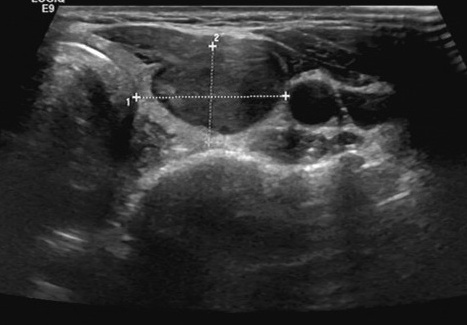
B-mode ultrasound of the thyroid.
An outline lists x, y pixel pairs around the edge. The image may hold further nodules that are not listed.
{"nodules": [{"outline": [154, 84, 154, 98, 171, 123, 193, 134, 211, 138, 250, 131, 266, 123, 276, 113, 281, 96, 278, 70, 272, 62, 205, 53, 177, 62]}], "biopsy": "benign"}